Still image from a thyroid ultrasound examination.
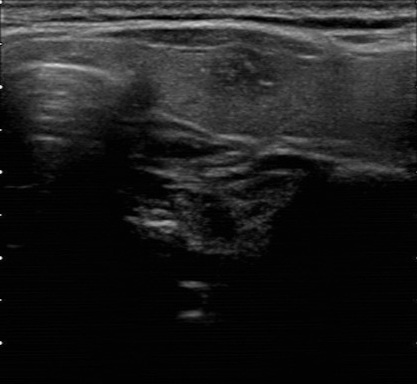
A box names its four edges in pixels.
Malignant nodule (needle biopsy): left=203, top=46, right=276, bottom=101.